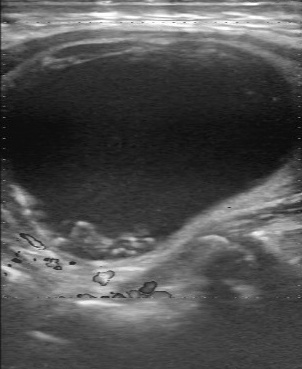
Thyroid ultrasound.
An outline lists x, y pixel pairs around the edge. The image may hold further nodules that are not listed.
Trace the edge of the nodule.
[0, 90, 4, 207, 25, 235, 71, 263, 115, 266, 160, 252, 209, 212, 272, 183, 302, 139, 300, 80, 265, 54, 226, 43, 76, 42, 33, 57]
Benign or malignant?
Cytology from needle biopsy was benign.